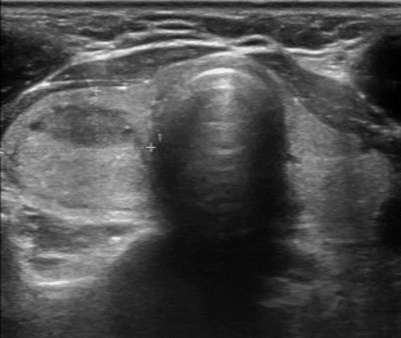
B-mode ultrasound of the thyroid.
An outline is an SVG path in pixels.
nodule: M1 169L13 187L31 199L103 216L119 211L145 214L157 194L153 166L133 113L105 104L63 102L49 107L20 129Z
biopsy: benign